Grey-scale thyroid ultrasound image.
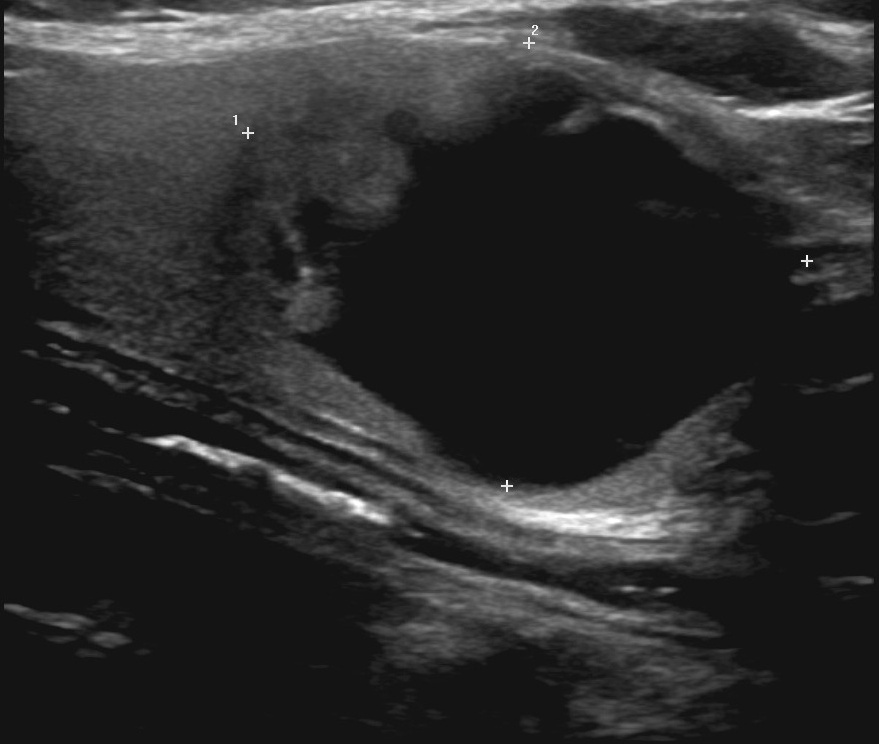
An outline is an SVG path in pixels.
Finding: Thyroid nodule: M266 107L219 169L235 300L375 396L469 483L547 496L620 470L747 370L803 295L813 242L781 188L674 113L585 77L490 61Z.
Biopsy outcome: benign.